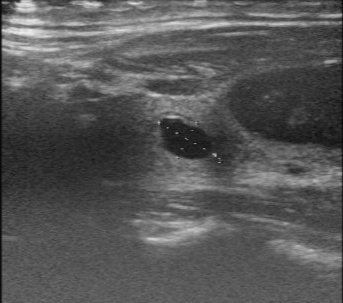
Grey-scale thyroid ultrasound image.
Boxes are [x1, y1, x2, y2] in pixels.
The nodule is at [150, 109, 237, 170]. Benign on needle biopsy.